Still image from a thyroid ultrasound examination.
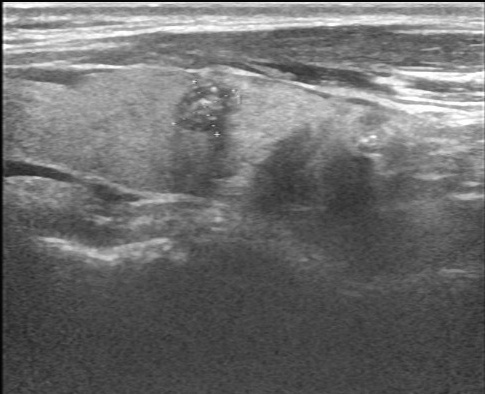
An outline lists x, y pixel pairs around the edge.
Location: [187, 69, 183, 76, 179, 97, 173, 108, 173, 126, 176, 129, 216, 137, 223, 133, 231, 116, 241, 110, 245, 98, 241, 91, 225, 78, 220, 69, 216, 67]
Cytology: malignant